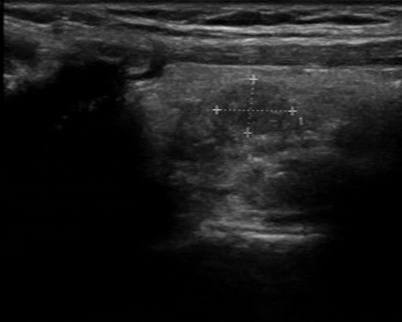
Thyroid sonogram, B-mode.
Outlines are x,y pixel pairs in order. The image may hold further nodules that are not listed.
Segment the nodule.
[218,95,215,107,218,124,237,133,259,138,273,136,286,130,296,118,298,105,288,97,277,84,254,79,237,80]
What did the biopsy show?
Biopsy result: benign.